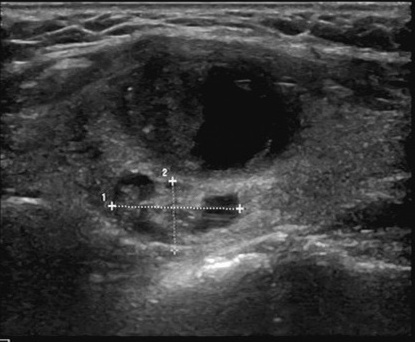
Thyroid sonogram, B-mode.
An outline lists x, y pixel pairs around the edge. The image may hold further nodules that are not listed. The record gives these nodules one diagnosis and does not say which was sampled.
{"nodules": [{"outline": [94, 209, 97, 215, 117, 230, 159, 244, 207, 242, 231, 232, 239, 216, 239, 205, 230, 192, 213, 183, 141, 176, 126, 179, 107, 189, 96, 198]}, {"outline": [118, 72, 117, 108, 125, 133, 138, 146, 171, 166, 211, 173, 254, 173, 271, 165, 292, 146, 298, 133, 300, 104, 296, 95, 262, 66, 147, 56, 124, 64]}], "recorded_diagnosis": "benign"}